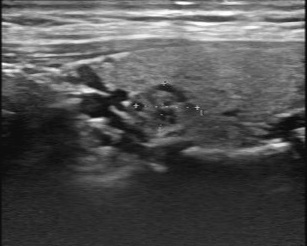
Grey-scale thyroid ultrasound image.
Calipers have been placed.
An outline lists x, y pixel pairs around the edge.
Finding: Thyroid nodule: [127, 102, 127, 113, 130, 120, 143, 130, 176, 130, 199, 121, 202, 116, 202, 112, 192, 93, 167, 82, 150, 84, 135, 90]. It spans about a quarter of the image width.
Biopsy outcome: benign.